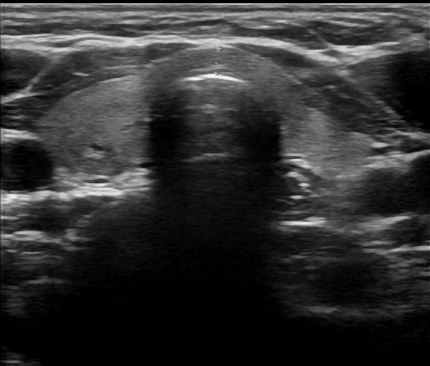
Thyroid sonogram, B-mode.
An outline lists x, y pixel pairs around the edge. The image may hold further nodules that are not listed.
Ultrasound: A nodule is marked at [76, 142, 74, 147, 76, 157, 80, 160, 88, 162, 101, 162, 108, 160, 115, 147, 111, 139, 97, 134, 83, 135]. Its width is about a tenth of the image's.
Diagnosis: malignant.